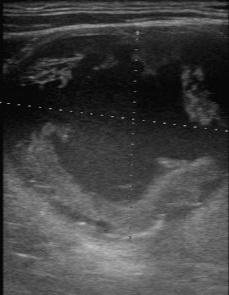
Grey-scale thyroid ultrasound image.
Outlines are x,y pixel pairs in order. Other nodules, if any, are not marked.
Location: [216,41,187,32,115,33,61,40,30,52,0,91,1,131,17,178,61,212,112,228,157,225,202,204,216,188,229,153,229,66]
Cytology: benign